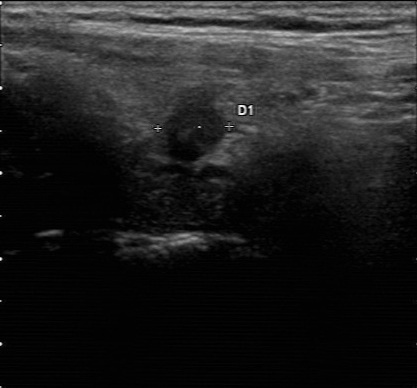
Still image from a thyroid ultrasound examination.
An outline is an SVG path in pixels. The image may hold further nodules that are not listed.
Findings: A focal thyroid nodule is seen at M214 102L198 99L169 106L160 115L155 128L157 143L162 153L175 161L194 163L218 149L227 139L229 125L226 115Z.
Cytology: malignant.